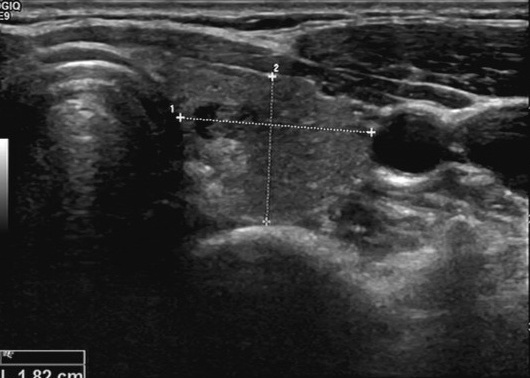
Neck ultrasound showing the thyroid, grey scale.
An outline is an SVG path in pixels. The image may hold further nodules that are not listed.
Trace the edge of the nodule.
M189 114V128L195 139L202 143L240 144L260 139L276 129L278 118L271 106L257 100H208L192 107Z
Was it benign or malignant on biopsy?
Benign.